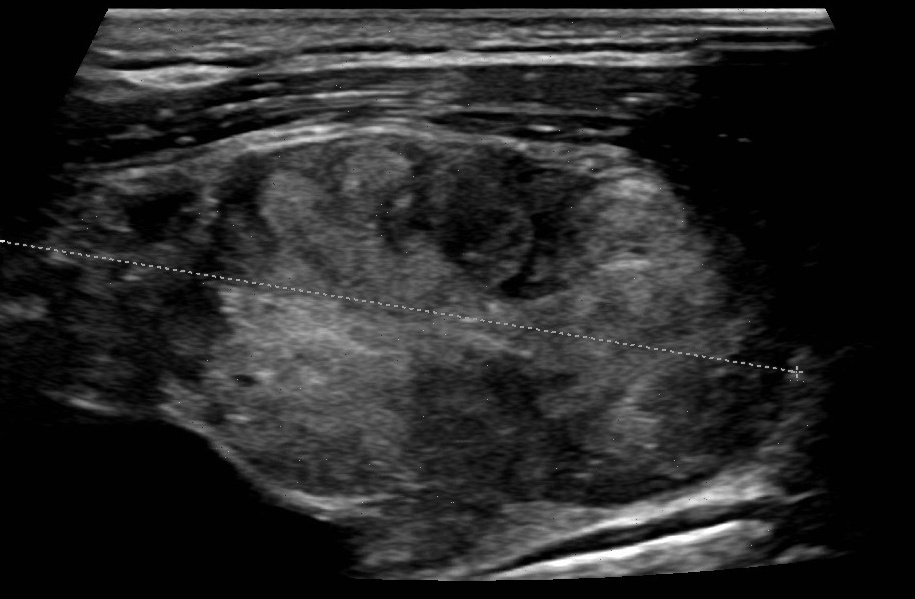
Still image from a thyroid ultrasound examination.
Calipers have been placed.
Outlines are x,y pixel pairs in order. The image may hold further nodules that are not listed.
A nodule is marked at [377,189,368,218,382,259,399,268,428,251,458,276,520,303,564,286,559,261,583,256,590,247,577,222,598,179,552,158,535,158,501,138,431,145]. Needle biopsy: malignant.